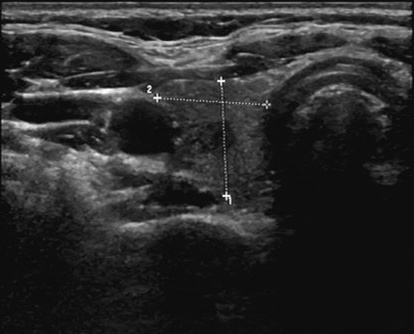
B-mode thyroid ultrasound.
Calipers are visible.
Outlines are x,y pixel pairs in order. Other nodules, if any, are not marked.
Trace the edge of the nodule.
[223,116,217,118,198,134,200,151,215,159,227,152,237,143,236,128,229,118]
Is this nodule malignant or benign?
Recorded diagnosis: malignant.